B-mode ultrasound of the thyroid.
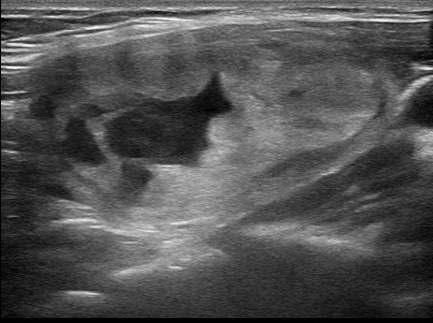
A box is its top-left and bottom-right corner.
The nodule is at (35, 32), (384, 211). Benign on needle biopsy.